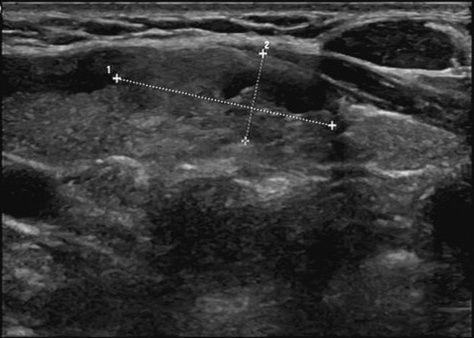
Grey-scale thyroid ultrasound image.
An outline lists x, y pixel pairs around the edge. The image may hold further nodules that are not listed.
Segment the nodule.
[116, 79, 116, 108, 129, 128, 143, 139, 175, 151, 227, 159, 284, 160, 314, 153, 331, 140, 334, 125, 327, 89, 299, 65, 266, 49, 204, 46, 160, 50, 128, 63]
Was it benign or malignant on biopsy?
Cytology from needle biopsy was benign.